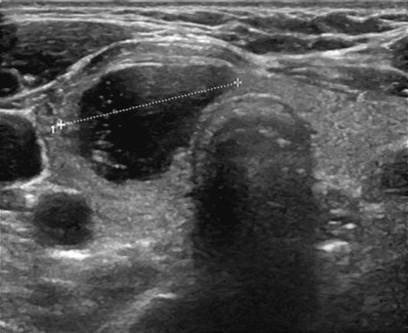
Still image from a thyroid ultrasound examination.
Calipers are visible.
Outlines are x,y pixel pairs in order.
Ultrasound: A focal thyroid nodule is seen at [238,73,213,59,123,54,46,84,30,97,30,114,53,174,83,185,130,191,163,182,183,168,200,131,233,98,239,87].
Biopsy: benign.